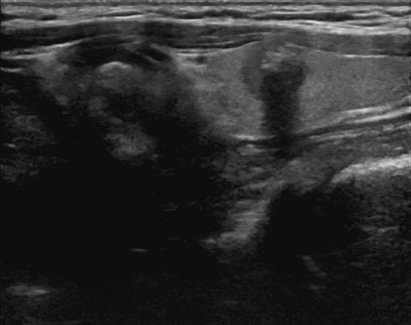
Grey-scale thyroid ultrasound image.
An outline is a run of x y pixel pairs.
Nodule: 310 50 290 40 267 39 248 44 237 61 239 85 247 95 256 101 270 102 287 98 301 91 314 79 315 63
Biopsy result: malignant